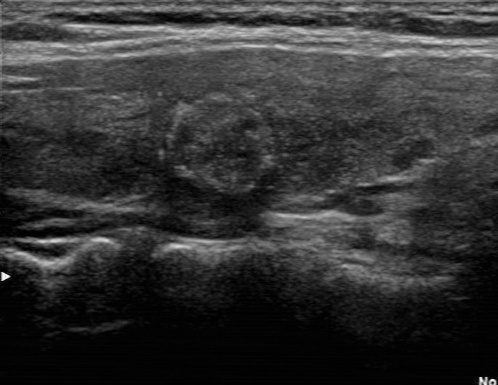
B-mode thyroid ultrasound.
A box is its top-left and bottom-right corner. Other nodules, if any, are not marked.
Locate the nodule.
(65, 70), (455, 242)
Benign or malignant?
Malignant.